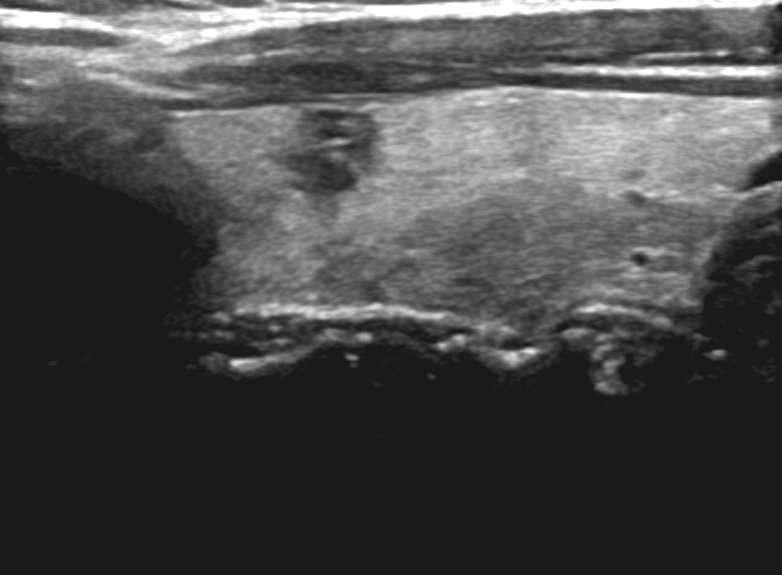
Still image from a thyroid ultrasound examination.
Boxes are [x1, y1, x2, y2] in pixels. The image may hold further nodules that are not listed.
Findings: Thyroid nodule: [279, 111, 377, 194].
Cytology: malignant.